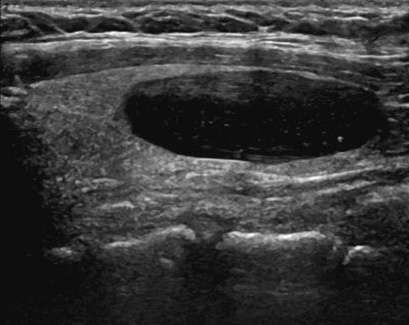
Thyroid sonogram, B-mode.
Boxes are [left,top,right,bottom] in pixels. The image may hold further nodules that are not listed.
Nodule: [113,68,390,165]
Biopsy result: benign